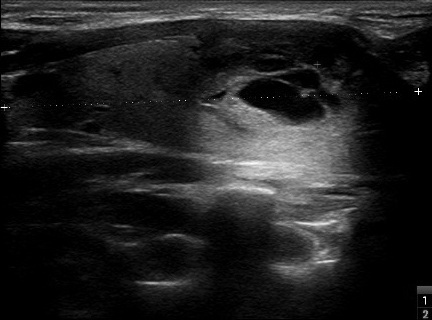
Still image from a thyroid ultrasound examination.
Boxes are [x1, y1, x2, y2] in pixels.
Thyroid nodule: [194, 30, 352, 134]. Benign on needle biopsy.